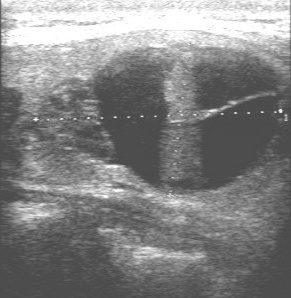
B-mode thyroid ultrasound.
The image carries calipers.
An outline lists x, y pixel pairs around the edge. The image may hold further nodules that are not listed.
Benign nodule (needle biopsy): [282, 74, 258, 53, 217, 45, 112, 53, 85, 81, 48, 82, 33, 123, 34, 164, 44, 176, 66, 181, 107, 164, 125, 165, 170, 193, 215, 193, 264, 165, 280, 145, 287, 116].